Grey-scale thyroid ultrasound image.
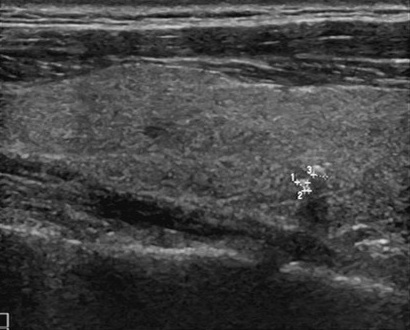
Calipers are visible.
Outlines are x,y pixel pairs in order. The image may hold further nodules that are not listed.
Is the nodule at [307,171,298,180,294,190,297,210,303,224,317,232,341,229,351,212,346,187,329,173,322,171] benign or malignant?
Benign.